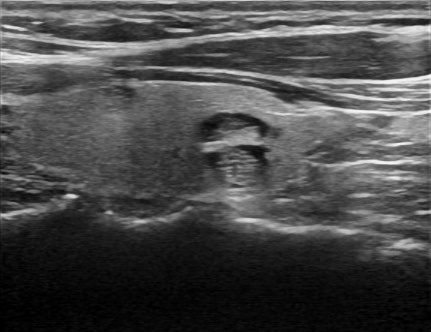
Thyroid sonogram, B-mode.
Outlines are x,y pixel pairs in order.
Findings: Thyroid nodule: [197,121,195,150,204,169,224,197,238,199,275,195,277,178,284,162,274,150,284,125,271,123,249,111,220,109].
Cytology: malignant.